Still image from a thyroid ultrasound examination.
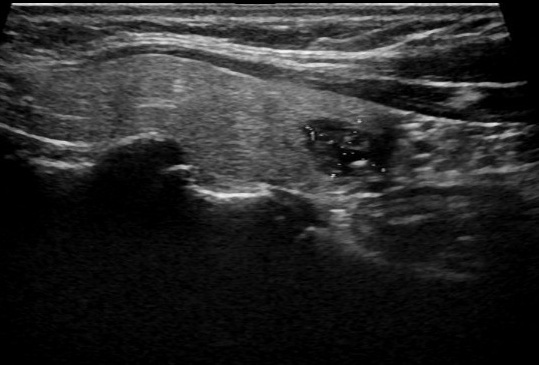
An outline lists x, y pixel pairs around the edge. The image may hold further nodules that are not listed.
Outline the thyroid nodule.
[301, 124, 300, 142, 314, 169, 329, 178, 329, 186, 346, 188, 388, 180, 392, 172, 390, 157, 400, 149, 398, 128, 373, 125, 362, 120, 347, 120, 338, 115, 311, 117]
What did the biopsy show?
Benign.